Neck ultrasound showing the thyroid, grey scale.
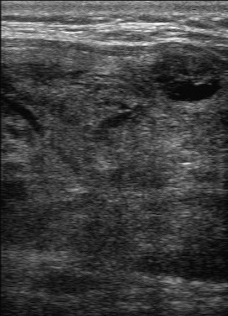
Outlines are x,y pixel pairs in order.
Nodule: [152,66,152,72,164,93,176,101,204,101,214,95,225,85,220,75,194,59,185,58,178,54,167,52]
Biopsy result: benign